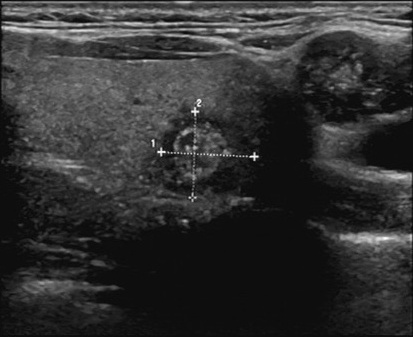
B-mode ultrasound of the thyroid.
The image carries calipers.
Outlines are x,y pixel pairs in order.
A nodule is marked at [172,119,160,140,159,154,165,172,177,189,189,196,200,198,223,195,246,184,256,175,256,150,248,133,239,125,219,116,199,112]. Cytology from needle biopsy was malignant.